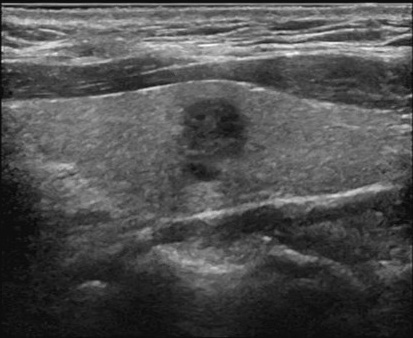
Grey-scale thyroid ultrasound image.
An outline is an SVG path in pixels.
Findings: There is a thyroid nodule at M204 95L182 103L177 114L176 146L185 169L197 180L217 183L228 178L236 166L252 133V118L239 107L233 98Z.
Cytology: malignant.